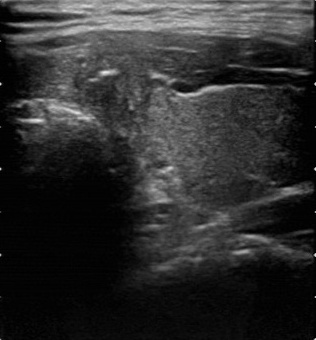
Thyroid sonogram, B-mode.
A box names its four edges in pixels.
The nodule is at left=69, top=34, right=154, bottom=122. It was malignant on biopsy.